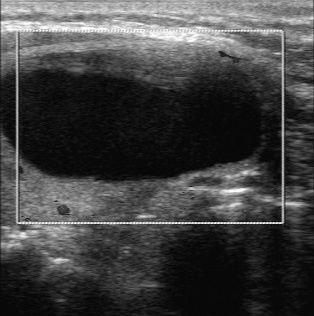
Ultrasound image of the thyroid gland.
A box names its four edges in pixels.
Ultrasound: A nodule is marked at left=0, top=38, right=285, bottom=188.
Biopsy: benign.